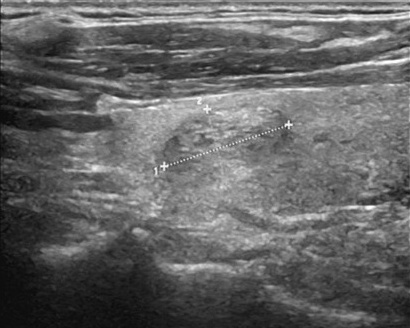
Thyroid sonogram, B-mode.
Calipers have been placed.
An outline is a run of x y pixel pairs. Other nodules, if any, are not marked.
There is a thyroid nodule at 281 117 271 109 257 105 203 108 179 125 165 151 167 162 178 174 204 184 224 181 244 171 264 165 281 150 285 135. Needle biopsy: benign.